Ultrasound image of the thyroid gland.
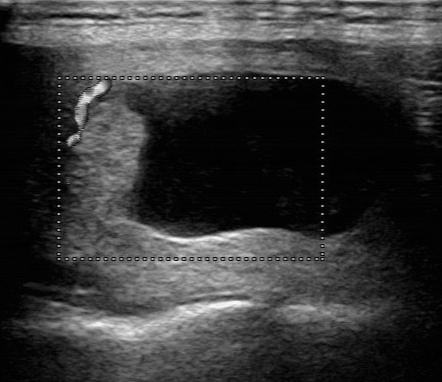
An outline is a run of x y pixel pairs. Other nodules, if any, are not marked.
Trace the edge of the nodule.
68 109 62 191 73 236 89 254 138 267 313 271 356 260 406 213 424 155 423 116 405 93 326 65 116 66 84 82
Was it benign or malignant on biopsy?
Needle biopsy: benign.